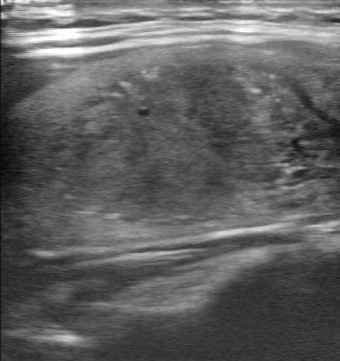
Grey-scale thyroid ultrasound image.
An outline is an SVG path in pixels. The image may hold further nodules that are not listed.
nodule: M40 156L45 200L75 220L174 228L340 213V124L288 72L258 62L182 59L110 76L72 102Z
biopsy: malignant